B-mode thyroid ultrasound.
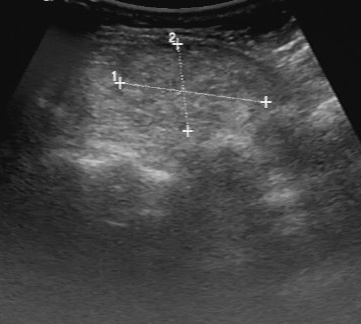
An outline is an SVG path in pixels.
Nodule: M119 67V85L123 94L153 119L179 130L202 134L231 131L260 116L268 101L265 76L248 60L220 48L176 43L151 45L128 55Z
Biopsy result: benign